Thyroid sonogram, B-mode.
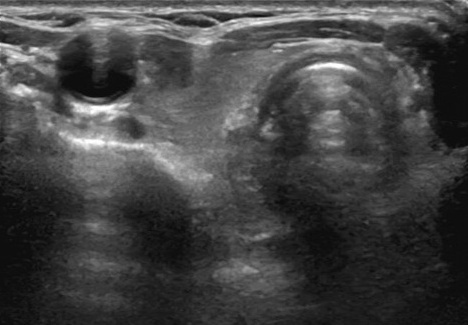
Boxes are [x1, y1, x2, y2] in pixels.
The nodule is at [136, 36, 195, 90]. Biopsy result: malignant.